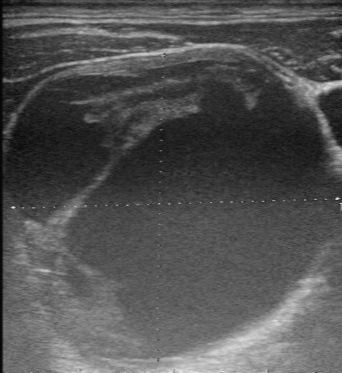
Still image from a thyroid ultrasound examination.
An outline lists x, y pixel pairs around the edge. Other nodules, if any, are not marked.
{"nodules": [{"outline": [285, 74, 241, 53, 198, 49, 60, 68, 21, 96, 6, 146, 10, 211, 39, 291, 77, 347, 165, 359, 254, 321, 312, 272, 341, 192, 321, 119]}], "biopsy": "benign"}